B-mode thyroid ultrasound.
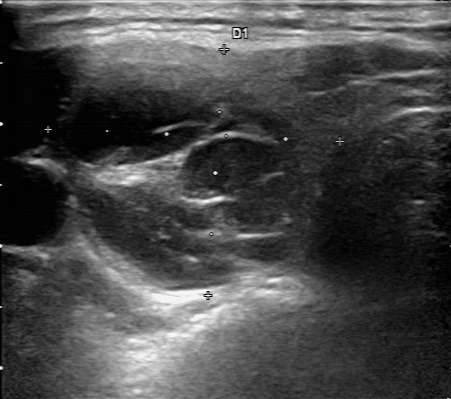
The image carries calipers.
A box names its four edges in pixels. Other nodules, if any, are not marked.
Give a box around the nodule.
left=57, top=57, right=311, bottom=290
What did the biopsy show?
Malignant.